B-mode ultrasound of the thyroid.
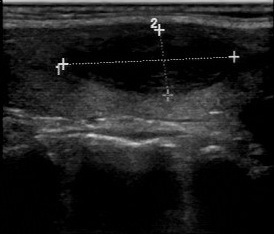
Calipers have been placed.
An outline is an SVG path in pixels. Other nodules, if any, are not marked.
There is a thyroid nodule at M238 50L226 39L196 26L155 25L75 40L64 44L59 59L67 75L98 89L130 96H176L204 88L224 77L238 59Z. Its width is about two thirds of the image's. It was benign on biopsy.